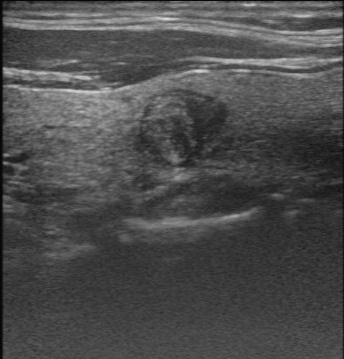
Grey-scale thyroid ultrasound image.
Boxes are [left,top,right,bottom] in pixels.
Findings: Thyroid nodule: [133,87,224,167].
Cytology: benign.